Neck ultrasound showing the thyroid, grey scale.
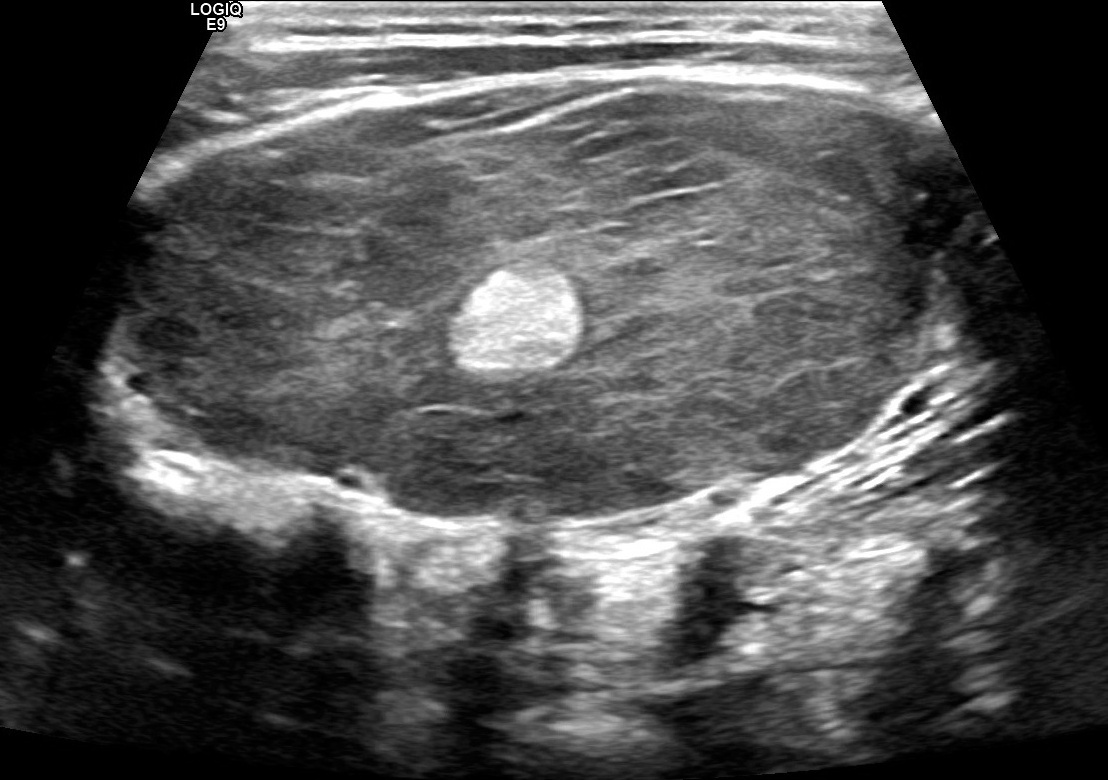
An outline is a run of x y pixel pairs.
Thyroid nodule: 954 254 914 112 862 84 514 81 193 152 144 201 93 357 159 421 162 451 530 536 564 520 678 534 873 426 938 358. Its width is about three quarters of the image's. It was benign on biopsy.